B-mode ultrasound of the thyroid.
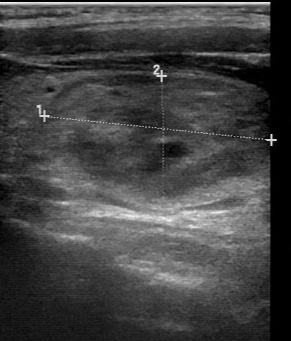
Calipers have been placed.
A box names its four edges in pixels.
Benign nodule (needle biopsy): left=38, top=69, right=269, bottom=203. Its width is about three quarters of the image's.